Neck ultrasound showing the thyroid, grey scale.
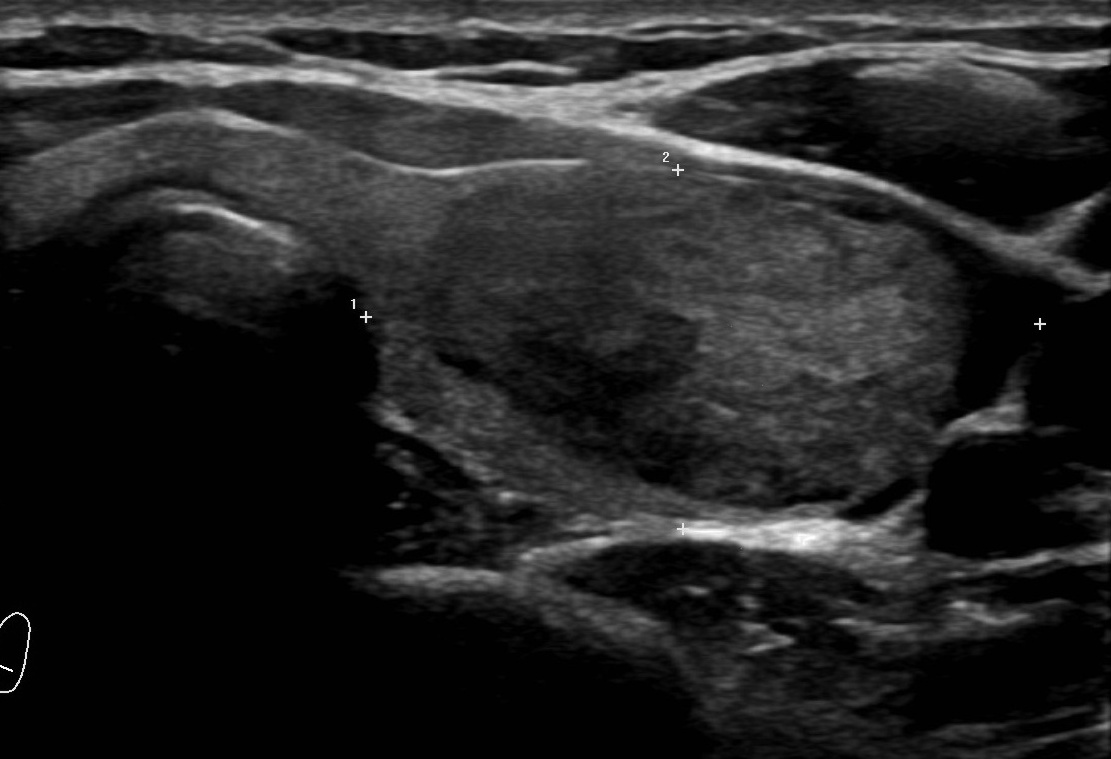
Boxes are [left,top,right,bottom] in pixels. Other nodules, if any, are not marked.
Nodule: [412,164,1058,527]
Biopsy result: benign